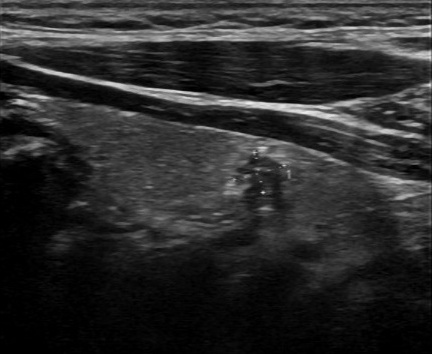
Neck ultrasound showing the thyroid, grey scale.
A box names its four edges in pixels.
nodule: left=233, top=154, right=290, bottom=222
biopsy: malignant